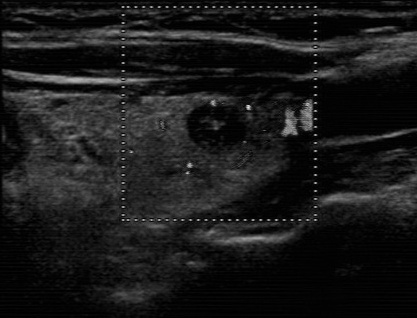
Ultrasound image of the thyroid gland.
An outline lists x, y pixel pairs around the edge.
Biopsy-proven benign nodule at [186, 116, 187, 135, 205, 154, 237, 154, 288, 146, 303, 139, 311, 123, 310, 106, 301, 99, 209, 98, 191, 107]. Its width is about a third of the image's.